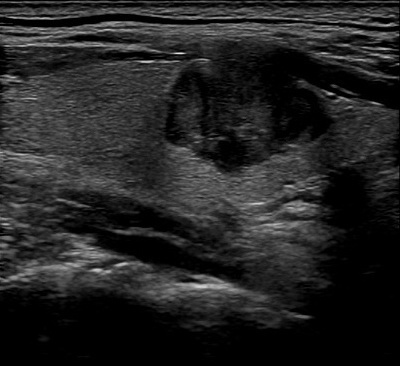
B-mode ultrasound of the thyroid.
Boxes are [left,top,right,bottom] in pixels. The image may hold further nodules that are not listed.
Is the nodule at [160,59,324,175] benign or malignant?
Malignant.